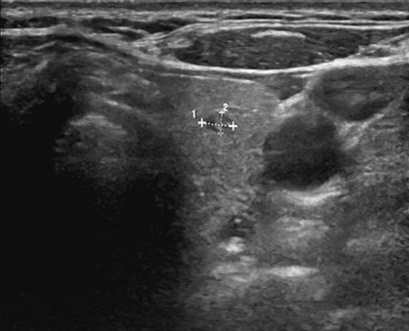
Still image from a thyroid ultrasound examination.
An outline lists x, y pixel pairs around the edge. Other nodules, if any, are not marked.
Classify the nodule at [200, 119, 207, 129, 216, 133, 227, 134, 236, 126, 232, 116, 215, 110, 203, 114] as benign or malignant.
Benign.